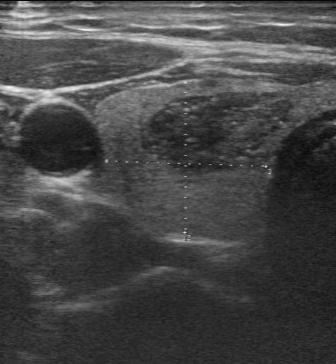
Grey-scale thyroid ultrasound image.
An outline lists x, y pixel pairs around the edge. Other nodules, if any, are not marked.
{"nodules": [{"outline": [293, 101, 273, 91, 177, 95, 160, 105, 141, 124, 143, 149, 165, 166, 191, 173, 230, 173, 248, 166, 263, 167, 274, 157, 268, 140, 288, 121]}], "biopsy": "benign"}